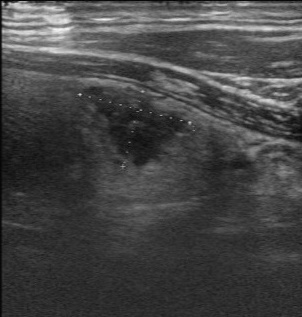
Grey-scale thyroid ultrasound image.
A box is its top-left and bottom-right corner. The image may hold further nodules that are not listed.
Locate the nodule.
(81, 81), (192, 172)
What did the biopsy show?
Malignant.